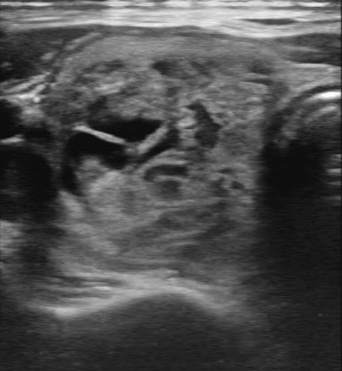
Grey-scale thyroid ultrasound image.
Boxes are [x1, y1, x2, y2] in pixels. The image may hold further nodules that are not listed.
Location: [42, 52, 284, 272]
Cytology: benign